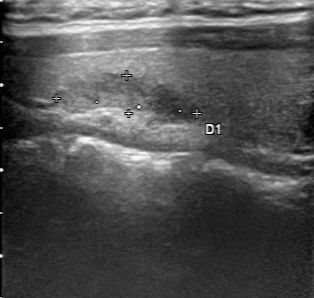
Thyroid sonogram, B-mode.
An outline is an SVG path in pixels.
Benign nodule (needle biopsy): M54 87L53 106L72 115L116 110L136 124L151 128L193 126L201 120L198 104L177 88L135 73L81 69L64 76Z.